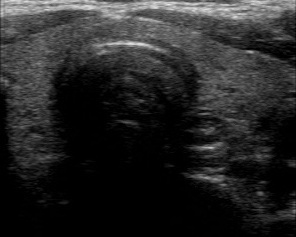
Still image from a thyroid ultrasound examination.
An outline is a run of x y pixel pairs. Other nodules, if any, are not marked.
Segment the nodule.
296 98 275 99 250 114 249 128 260 153 227 150 228 183 235 197 249 211 266 215 296 216
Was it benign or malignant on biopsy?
Benign.